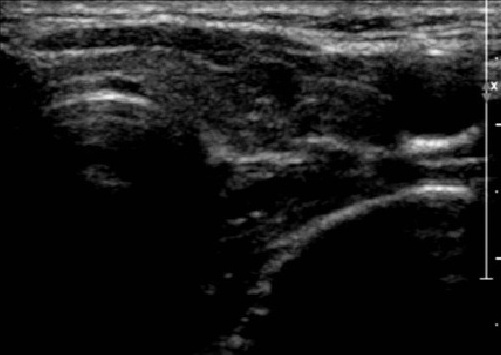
Still image from a thyroid ultrasound examination.
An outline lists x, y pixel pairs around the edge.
Malignant nodule (needle biopsy): [214, 72, 213, 93, 219, 105, 236, 124, 261, 139, 276, 139, 283, 132, 292, 111, 302, 97, 301, 66, 289, 58, 264, 56, 246, 59, 226, 70]. It spans about a sixth of the image width.